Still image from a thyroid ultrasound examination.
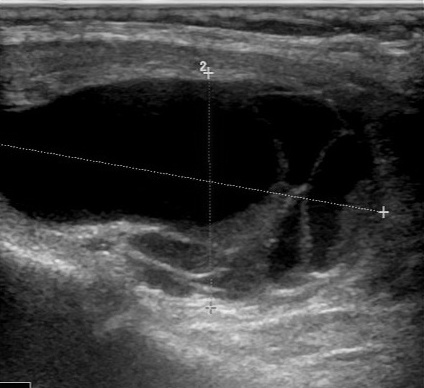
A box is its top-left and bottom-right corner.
Findings: The nodule is at (0, 61), (388, 313).
Cytology: benign.